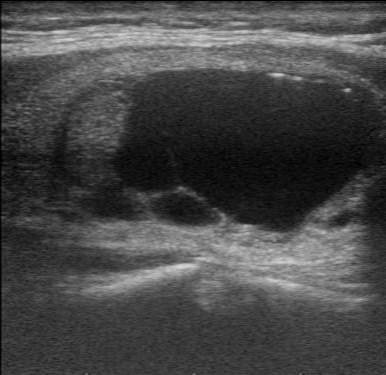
Grey-scale thyroid ultrasound image.
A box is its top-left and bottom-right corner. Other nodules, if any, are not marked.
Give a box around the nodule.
(56, 68), (382, 237)
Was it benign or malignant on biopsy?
Needle biopsy: benign.